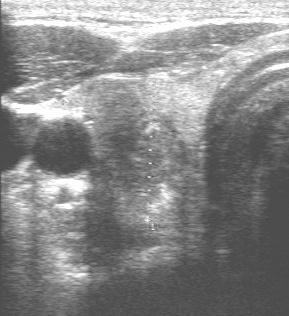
Thyroid sonogram, B-mode.
Calipers have been placed.
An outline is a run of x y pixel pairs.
Nodule: 89 79 84 96 87 121 111 182 120 191 152 200 164 195 190 167 190 153 175 122 169 116 152 114 122 86 102 76
Biopsy result: malignant